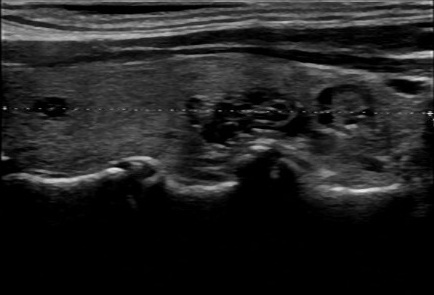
B-mode thyroid ultrasound.
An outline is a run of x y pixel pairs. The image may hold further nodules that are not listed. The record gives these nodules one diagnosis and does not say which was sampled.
There are three marked nodules (left to right): 29 106 30 112 34 115 52 120 57 120 67 116 72 111 74 104 71 98 57 94 47 94 37 98 31 102; 183 122 196 155 203 162 218 162 265 151 289 139 303 122 307 111 300 97 286 92 205 90 195 92 186 99; 319 90 315 97 316 119 319 125 327 130 345 136 362 134 372 128 380 115 378 94 372 86 360 81 341 81 332 83. The diagnosis recorded for this image is benign.